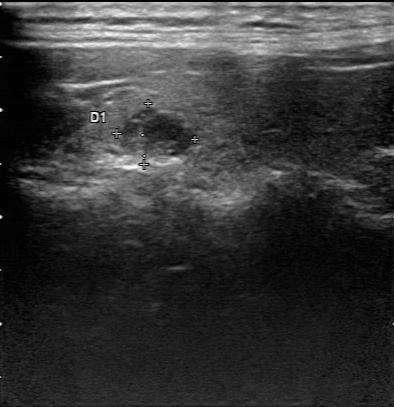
Thyroid sonogram, B-mode.
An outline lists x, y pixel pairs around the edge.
A thyroid nodule, malignant on biopsy, at [116, 138, 117, 148, 120, 154, 150, 163, 169, 163, 183, 155, 199, 141, 196, 125, 190, 120, 182, 108, 164, 106, 145, 106, 135, 111, 123, 121].